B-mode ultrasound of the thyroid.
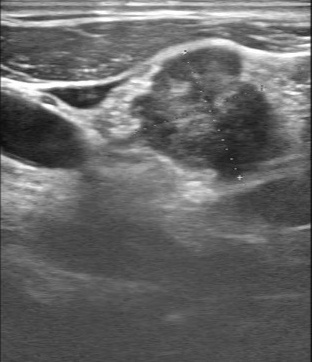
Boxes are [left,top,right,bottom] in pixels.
There is a thyroid nodule at [128,44,305,187]. It spans about three fifths of the image width. Cytology from needle biopsy was malignant.